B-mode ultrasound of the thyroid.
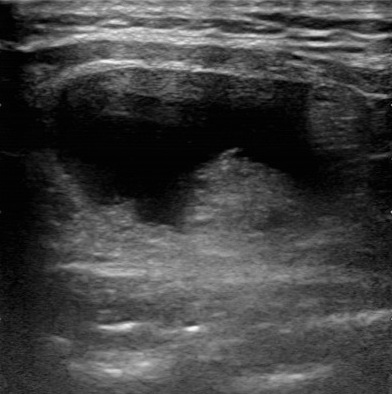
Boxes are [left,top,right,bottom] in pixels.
A thyroid nodule, benign on biopsy, at [47,67,392,249].